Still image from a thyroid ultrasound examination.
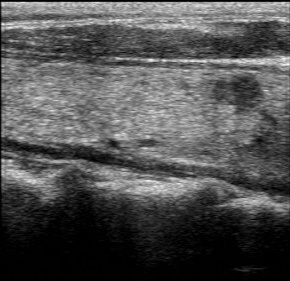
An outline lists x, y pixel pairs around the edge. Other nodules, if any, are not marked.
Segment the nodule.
[192, 85, 199, 101, 216, 110, 228, 114, 244, 115, 256, 113, 265, 103, 265, 96, 258, 76, 253, 72, 226, 71, 219, 73, 207, 73, 198, 77]
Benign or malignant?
Malignant.